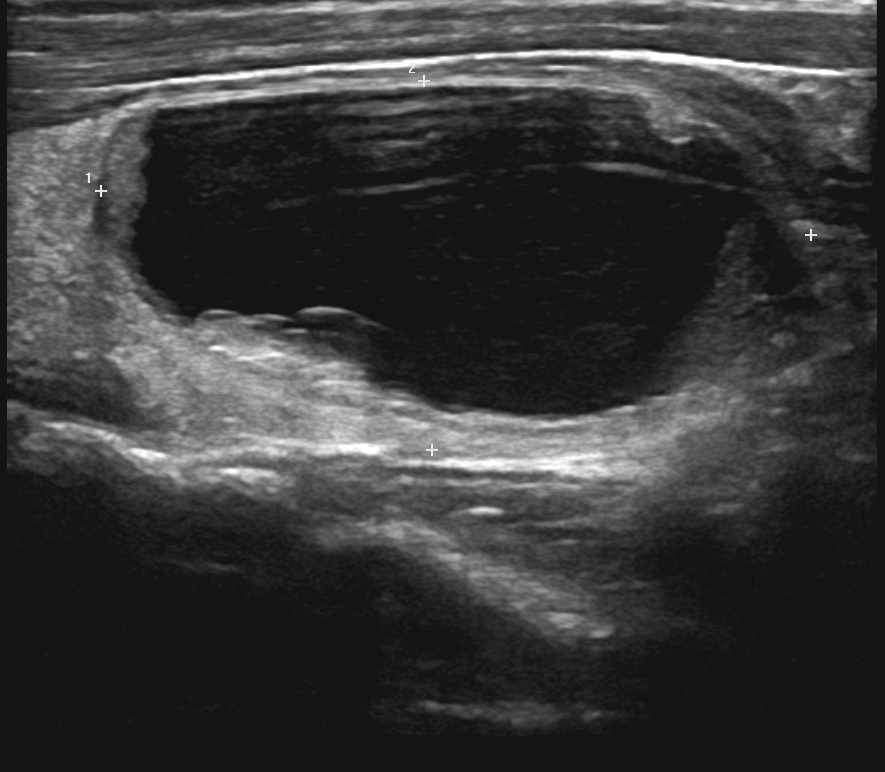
B-mode ultrasound of the thyroid.
Calipers are visible.
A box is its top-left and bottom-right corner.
Findings: Thyroid nodule: (89, 86), (815, 430).
Cytology: benign.